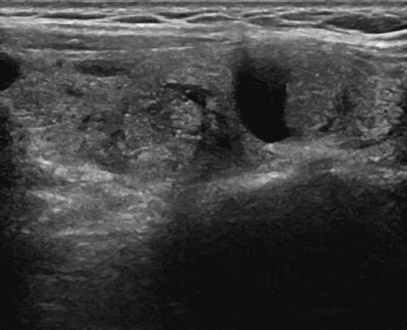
Neck ultrasound showing the thyroid, grey scale.
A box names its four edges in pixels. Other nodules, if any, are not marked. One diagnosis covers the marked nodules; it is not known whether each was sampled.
Two nodules are marked, from left to right: left=119, top=80, right=231, bottom=173; left=228, top=41, right=350, bottom=146. One diagnosis is recorded for this image: benign.